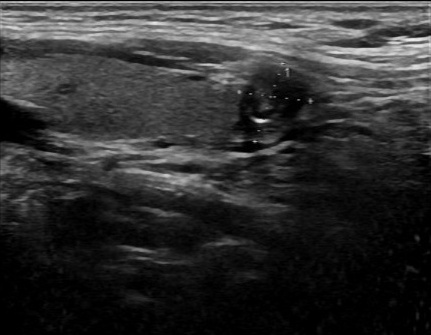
Still image from a thyroid ultrasound examination.
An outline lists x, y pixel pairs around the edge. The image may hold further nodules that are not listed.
{"nodules": [{"outline": [260, 58, 255, 60, 243, 85, 238, 106, 239, 118, 232, 125, 241, 133, 243, 140, 265, 145, 283, 139, 304, 105, 324, 104, 336, 97, 314, 86, 320, 79, 306, 75, 283, 61]}], "biopsy": "malignant"}